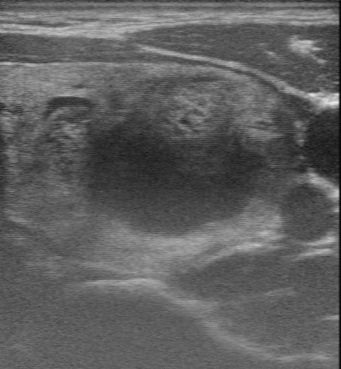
Neck ultrasound showing the thyroid, grey scale.
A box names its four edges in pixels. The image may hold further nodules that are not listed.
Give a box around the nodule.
left=51, top=75, right=287, bottom=238
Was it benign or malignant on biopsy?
Benign.